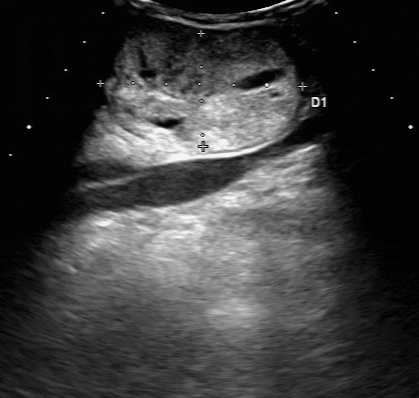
B-mode ultrasound of the thyroid.
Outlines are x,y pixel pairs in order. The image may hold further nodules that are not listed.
A nodule is marked at [304,56,290,31,276,20,207,29,149,26,119,40,104,70,102,101,120,130,175,156,253,151,281,136,299,118,306,103]. Cytology from needle biopsy was benign.